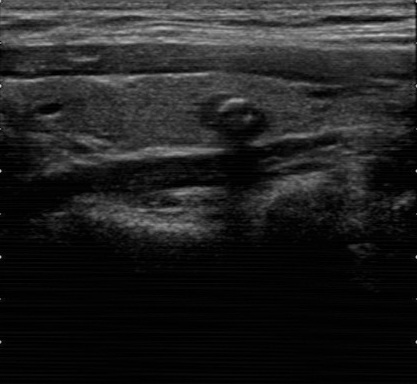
B-mode thyroid ultrasound.
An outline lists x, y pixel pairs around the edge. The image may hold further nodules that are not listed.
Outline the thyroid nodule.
[194, 115, 197, 126, 217, 134, 238, 134, 260, 130, 265, 125, 268, 117, 264, 107, 258, 102, 244, 94, 231, 91, 212, 91, 199, 101]
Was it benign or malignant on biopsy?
Malignant.